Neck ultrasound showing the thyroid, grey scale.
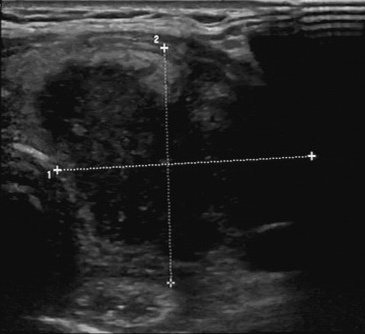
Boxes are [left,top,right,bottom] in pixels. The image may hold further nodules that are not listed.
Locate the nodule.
[31,34,319,288]
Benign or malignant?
Malignant.